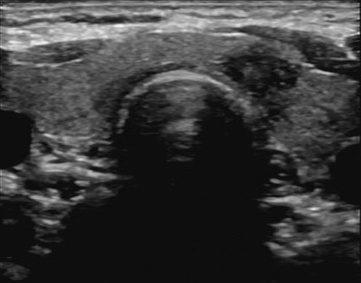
B-mode thyroid ultrasound.
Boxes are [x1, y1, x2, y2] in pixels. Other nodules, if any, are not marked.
There is a thyroid nodule at [220, 41, 299, 103].